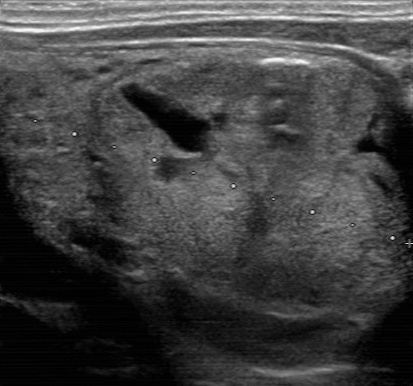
Grey-scale thyroid ultrasound image.
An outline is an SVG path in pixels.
Biopsy-proven benign nodule at M96 65L88 157L97 212L112 230L207 290L262 309L371 321L393 307L413 237L408 104L386 70L339 50L131 48L109 51Z. Its width is about three quarters of the image's.